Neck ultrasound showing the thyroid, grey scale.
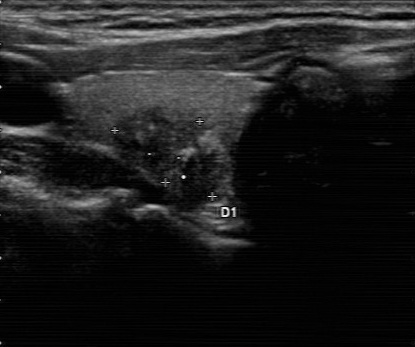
Calipers are visible.
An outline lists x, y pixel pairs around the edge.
Finding: A focal thyroid nodule is seen at [112, 122, 108, 143, 118, 151, 125, 166, 137, 170, 174, 202, 171, 211, 179, 218, 190, 221, 202, 213, 209, 203, 235, 194, 233, 158, 228, 145, 215, 125, 198, 109, 139, 103, 121, 112]. It spans about a third of the image width.
Biopsy outcome: malignant.